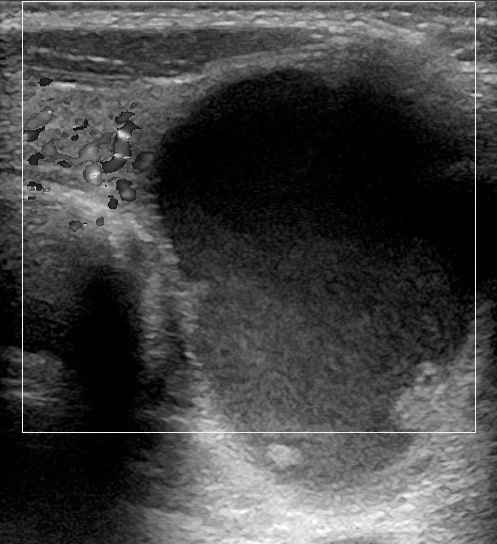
Thyroid ultrasound.
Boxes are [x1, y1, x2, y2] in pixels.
Findings: A focal thyroid nodule is seen at [135, 38, 488, 497].
Cytology: malignant.